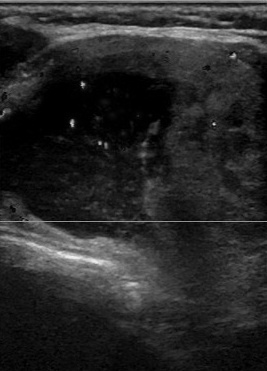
Grey-scale thyroid ultrasound image.
The image carries calipers.
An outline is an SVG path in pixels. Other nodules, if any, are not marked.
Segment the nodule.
M248 75L223 55L173 44L75 51L31 69L0 107V201L12 214L88 242L212 263L245 242L259 213L262 107Z
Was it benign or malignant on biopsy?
Biopsy result: benign.